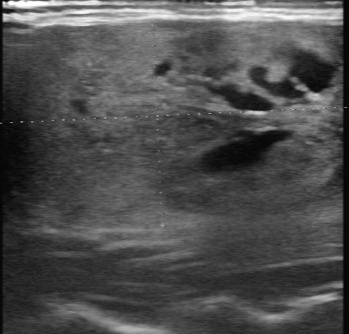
Still image from a thyroid ultrasound examination.
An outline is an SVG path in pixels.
Benign nodule (needle biopsy): M341 74L329 50L270 30L169 27L136 32L104 48L80 70L71 100L86 142L114 170L214 186L266 183L311 164L335 141L344 116Z. Its width is about three quarters of the image's.